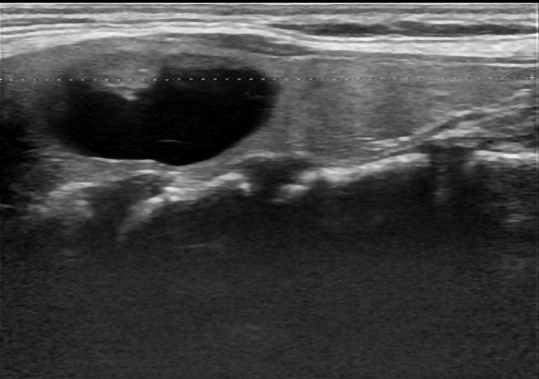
Thyroid sonogram, B-mode.
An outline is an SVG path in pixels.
There is a thyroid nodule at M42 101L45 127L69 152L111 164L186 165L205 162L259 129L275 111L279 96L273 78L240 57L94 51L67 63L48 81Z. Biopsy result: benign.